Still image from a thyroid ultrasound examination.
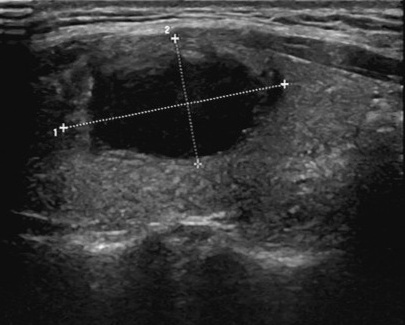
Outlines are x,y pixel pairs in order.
Findings: The nodule is at [61,104,62,131,78,146,112,158,185,170,226,155,261,129,284,79,268,63,217,42,156,36,128,41,86,59,71,76].
Cytology: benign.